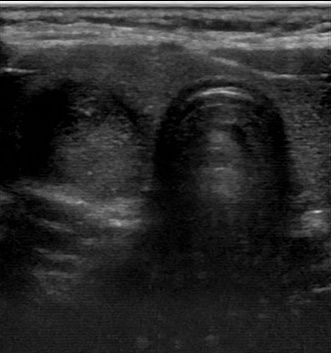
B-mode ultrasound of the thyroid.
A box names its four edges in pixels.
nodule: left=0, top=75, right=155, bottom=206
biopsy: malignant